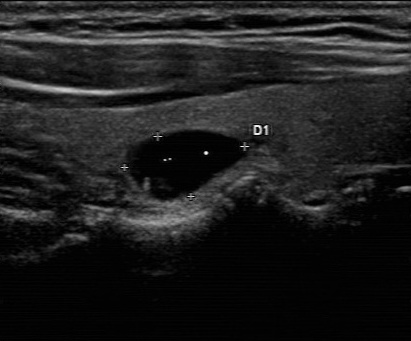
Thyroid sonogram, B-mode.
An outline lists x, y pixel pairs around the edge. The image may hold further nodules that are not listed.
{"nodules": [{"outline": [124, 178, 139, 198, 158, 203, 180, 203, 243, 160, 242, 138, 221, 130, 168, 130, 137, 138, 126, 151]}], "biopsy": "benign"}